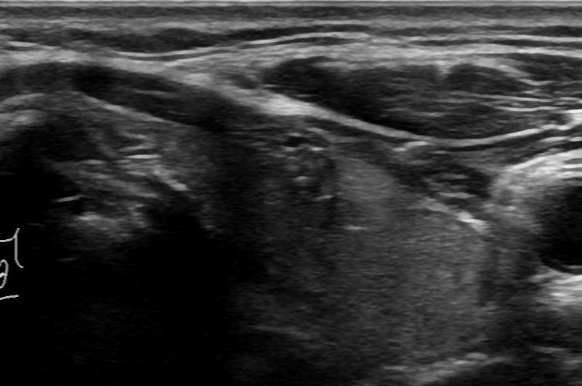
Still image from a thyroid ultrasound examination.
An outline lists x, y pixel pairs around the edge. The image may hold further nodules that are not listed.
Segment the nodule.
[217, 116, 215, 123, 225, 140, 259, 154, 256, 170, 274, 179, 276, 191, 285, 196, 284, 207, 306, 234, 336, 241, 342, 233, 344, 204, 342, 166, 333, 156, 333, 144, 319, 132, 295, 123, 277, 123, 253, 114]
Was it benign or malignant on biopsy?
Malignant on needle biopsy.